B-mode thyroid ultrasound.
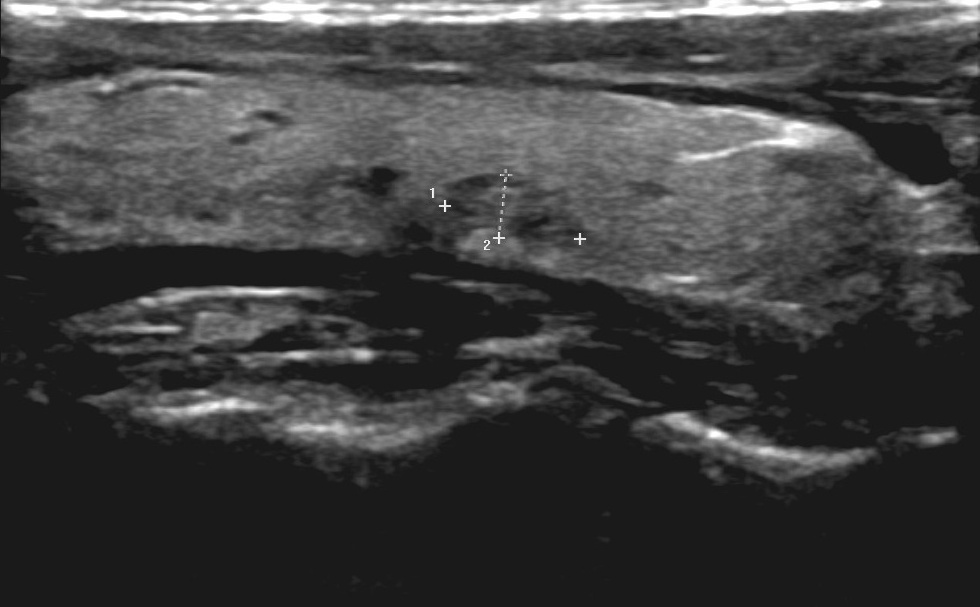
The image carries calipers.
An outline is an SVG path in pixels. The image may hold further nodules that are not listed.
Finding: A focal thyroid nodule is seen at M435 195L441 222L473 242L503 245L574 243L582 223L562 195L547 184L526 175H464Z. It spans about a sixth of the image width.
Biopsy outcome: benign.